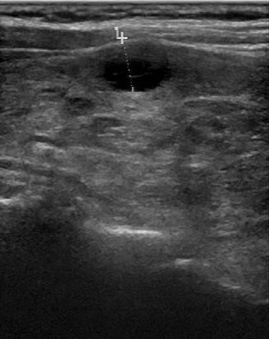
B-mode ultrasound of the thyroid.
The image carries calipers.
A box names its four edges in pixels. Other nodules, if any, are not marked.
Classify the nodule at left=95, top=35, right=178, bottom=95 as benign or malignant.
Benign.